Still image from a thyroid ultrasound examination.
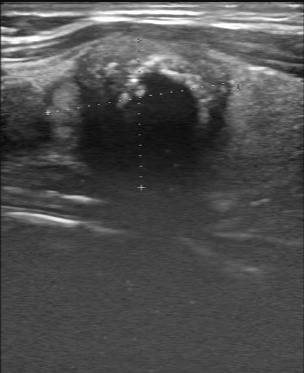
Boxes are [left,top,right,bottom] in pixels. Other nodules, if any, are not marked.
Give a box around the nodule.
[37,30,235,191]
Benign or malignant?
Malignant.